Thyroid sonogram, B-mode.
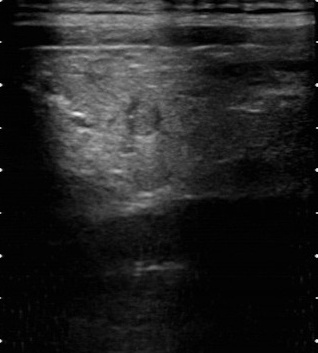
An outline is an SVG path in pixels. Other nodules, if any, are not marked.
Finding: A nodule is marked at M130 94L129 103L125 106L123 110V115L127 125V131L129 136L146 138L158 132L164 125L165 120L164 115L158 109L155 102Z.
Biopsy outcome: malignant.